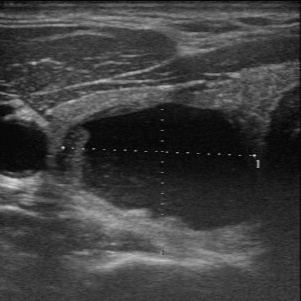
Still image from a thyroid ultrasound examination.
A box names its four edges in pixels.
Biopsy-proven benign nodule at left=63, top=87, right=264, bottom=258.